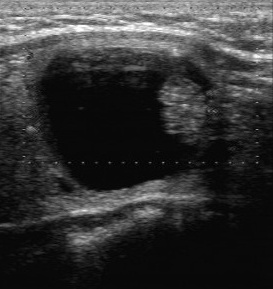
Still image from a thyroid ultrasound examination.
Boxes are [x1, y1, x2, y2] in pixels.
Thyroid nodule: [22, 46, 229, 194]. Benign on needle biopsy.